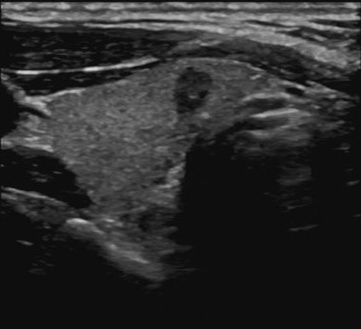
Neck ultrasound showing the thyroid, grey scale.
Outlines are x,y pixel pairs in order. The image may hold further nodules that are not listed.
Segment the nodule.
[192,62,184,65,180,72,174,76,171,93,171,114,178,121,183,120,189,114,201,110,206,104,212,88,212,75,199,69,197,65]
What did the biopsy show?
Biopsy result: malignant.